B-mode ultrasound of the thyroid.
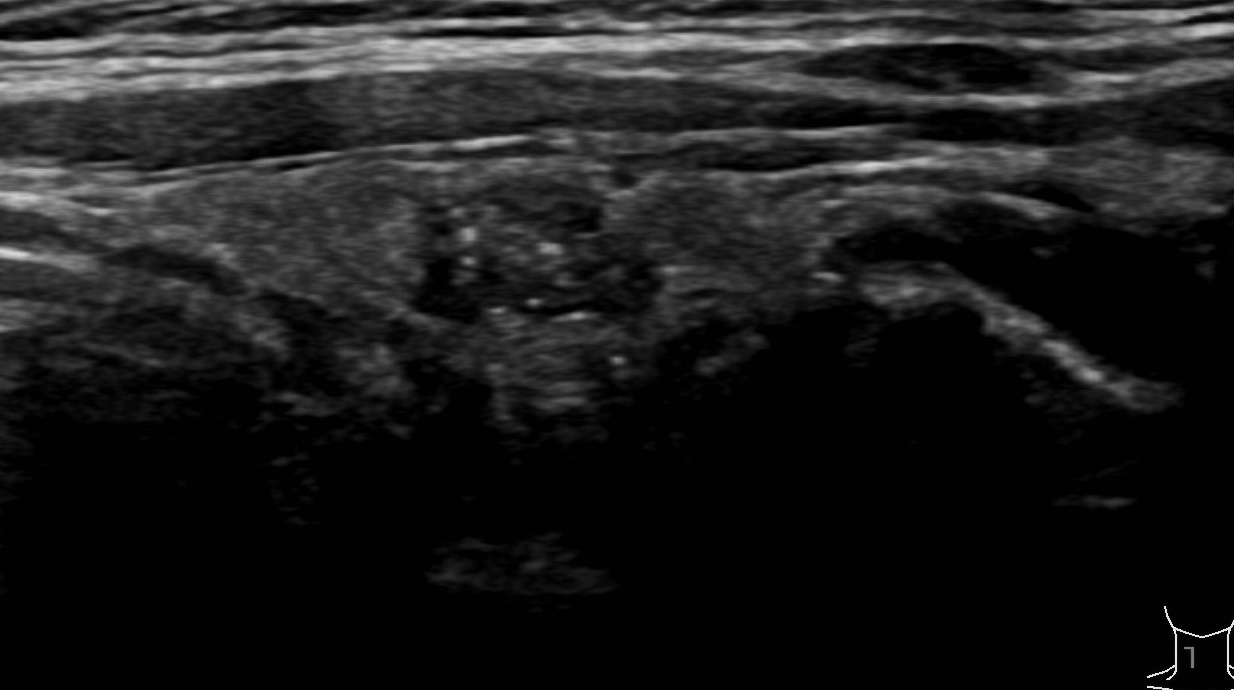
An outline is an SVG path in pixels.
Finding: The nodule is at M416 196L409 211L415 235L404 253L413 266L404 279V298L425 317L509 345L554 332L593 337L619 331L639 339L664 290L646 235L619 231L608 220L605 207L617 199L580 168L554 161L510 165Z.
Biopsy outcome: malignant.